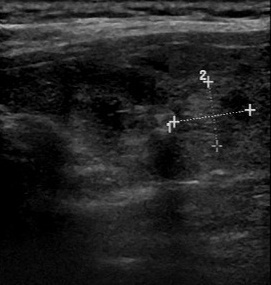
B-mode ultrasound of the thyroid.
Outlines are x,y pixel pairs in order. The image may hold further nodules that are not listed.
Benign nodule (needle biopsy): [186,82,178,91,173,118,178,130,188,138,205,147,220,148,228,145,248,127,251,119,251,106,236,91,216,82,204,80]. Its width is about a quarter of the image's.